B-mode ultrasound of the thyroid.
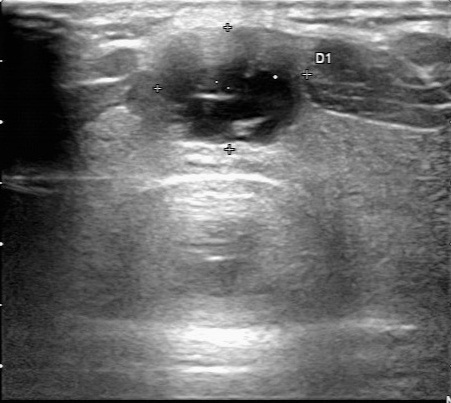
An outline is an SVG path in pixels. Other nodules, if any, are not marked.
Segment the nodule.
M153 48L144 65L146 80L167 133L185 146L229 153L273 151L290 142L311 115L310 55L292 34L266 26L198 25L163 39Z
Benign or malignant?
Malignant.